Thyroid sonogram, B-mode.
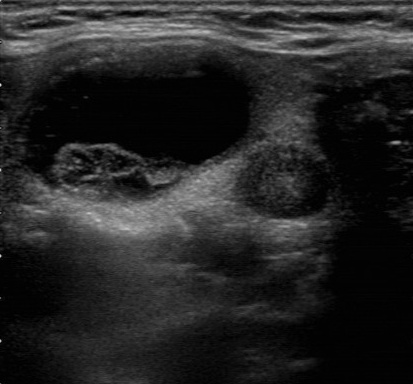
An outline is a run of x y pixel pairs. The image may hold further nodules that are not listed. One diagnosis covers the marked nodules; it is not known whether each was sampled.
Two nodules are marked, from left to right: 265 93 255 74 214 48 68 63 49 72 20 115 19 162 36 177 73 192 150 201 259 137; 262 148 245 162 239 176 240 193 245 208 266 217 280 219 301 219 316 212 322 203 325 165 320 154 293 143 272 144. The diagnosis recorded for this image is malignant.